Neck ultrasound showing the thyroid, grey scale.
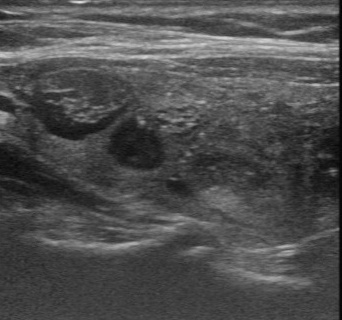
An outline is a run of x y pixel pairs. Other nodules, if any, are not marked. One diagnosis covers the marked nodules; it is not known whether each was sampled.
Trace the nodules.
There are three marked nodules (left to right): 137 77 101 65 63 69 25 78 20 96 31 119 51 133 88 140 125 115 136 94; 115 129 104 154 111 168 127 174 151 173 165 167 174 157 175 143 165 130 154 121 135 119; 252 110 228 115 193 142 174 169 179 194 236 231 265 232 296 208 312 172 313 144 290 119 278 112.
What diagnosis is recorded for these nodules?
One diagnosis is recorded for this image: benign.